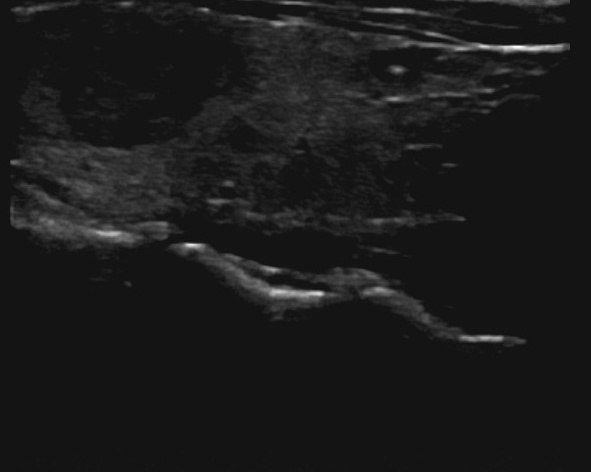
Still image from a thyroid ultrasound examination.
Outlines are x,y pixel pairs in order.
A focal thyroid nodule is seen at [249,56,230,24,192,9,78,7,49,11,22,25,10,44,8,84,23,122,62,143,124,143,175,130,219,111,247,87]. It spans about two fifths of the image width. Benign on needle biopsy.